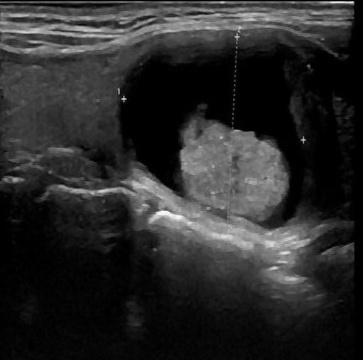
Neck ultrasound showing the thyroid, grey scale.
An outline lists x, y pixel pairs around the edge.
nodule: [139, 52, 120, 85, 114, 134, 121, 154, 144, 179, 205, 218, 258, 232, 288, 229, 323, 204, 344, 163, 346, 140, 333, 77, 314, 54, 279, 37, 227, 33, 171, 39]
biopsy: benign